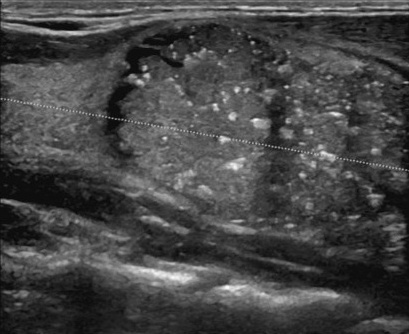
Thyroid sonogram, B-mode.
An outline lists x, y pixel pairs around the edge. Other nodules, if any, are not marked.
Malignant nodule (needle biopsy): [122, 46, 104, 85, 97, 136, 113, 171, 146, 183, 199, 227, 278, 236, 375, 274, 409, 278, 409, 67, 227, 13, 152, 23]. It spans about three quarters of the image width.